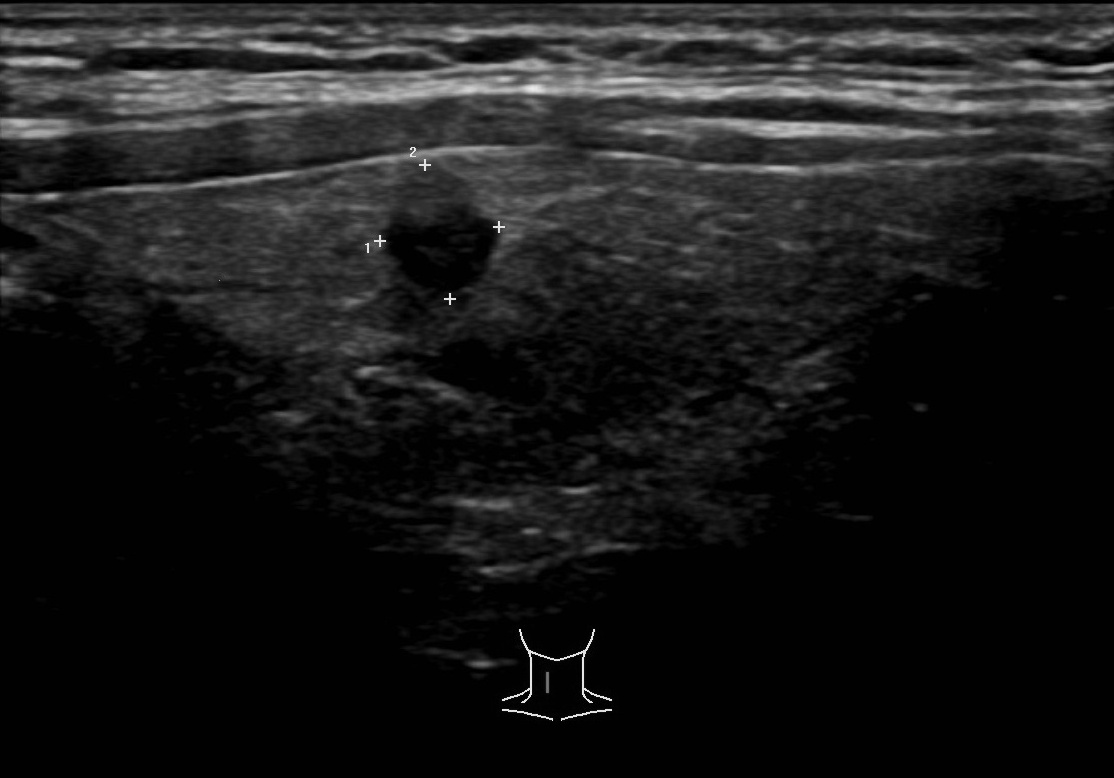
B-mode thyroid ultrasound.
The image carries calipers.
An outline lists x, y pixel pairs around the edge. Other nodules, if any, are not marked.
A thyroid nodule, malignant on biopsy, at [423, 160, 404, 180, 380, 236, 393, 269, 430, 306, 457, 306, 484, 281, 497, 256, 498, 229, 482, 208, 471, 183, 441, 166].